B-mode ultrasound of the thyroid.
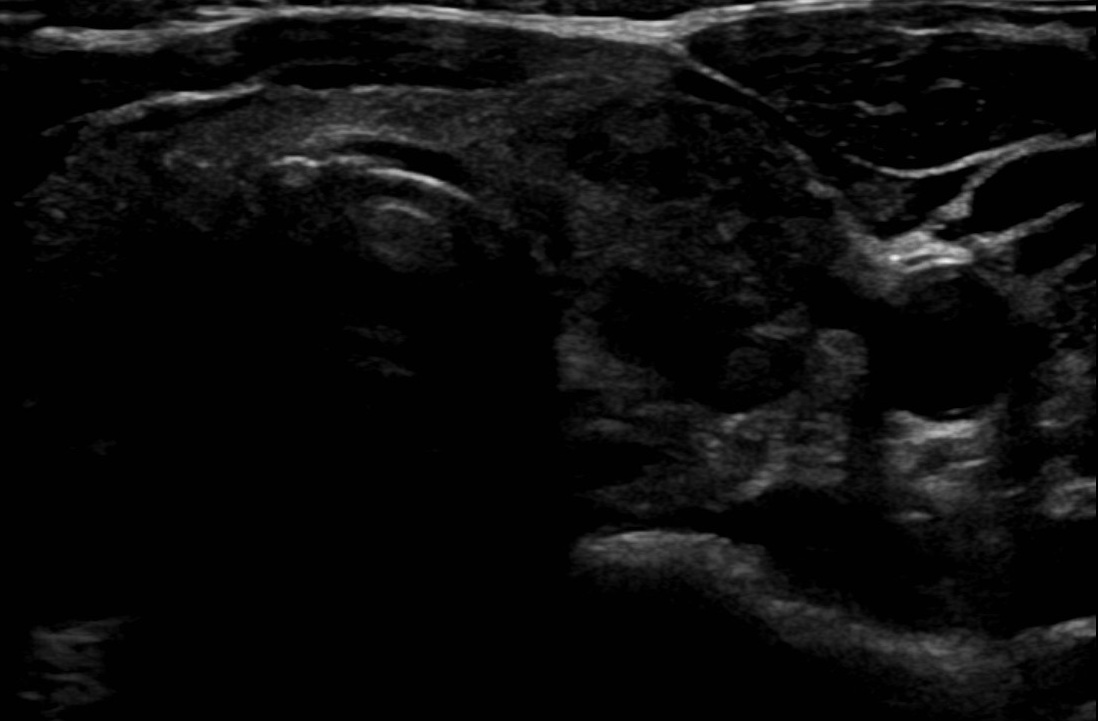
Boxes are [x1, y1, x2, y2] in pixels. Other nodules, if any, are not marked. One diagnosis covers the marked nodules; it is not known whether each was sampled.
{"nodules": [{"box": [560, 94, 756, 209]}, {"box": [594, 264, 794, 407]}], "recorded_diagnosis": "malignant"}